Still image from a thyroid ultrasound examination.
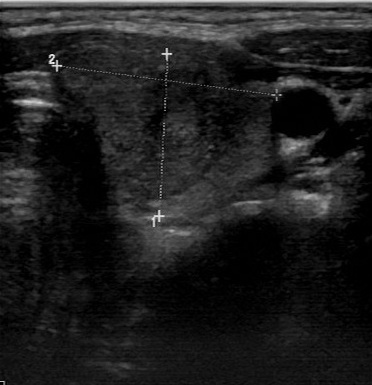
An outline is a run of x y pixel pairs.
Finding: A nodule is marked at 200 59 193 67 150 67 142 71 135 94 135 111 143 123 137 134 143 165 165 169 183 181 200 180 214 173 220 158 232 152 260 117 260 101 243 84 221 80 210 64. Its width is about a third of the image's.
Biopsy outcome: malignant.